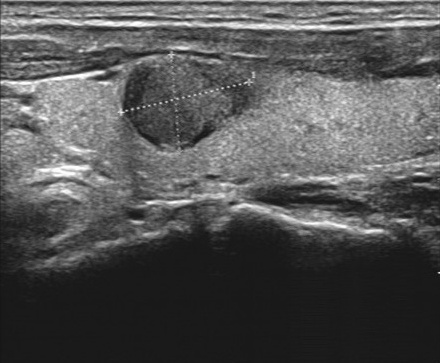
Still image from a thyroid ultrasound examination.
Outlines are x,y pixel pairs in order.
A focal thyroid nodule is seen at [118,113,129,135,142,148,155,155,173,155,193,149,244,116,261,117,267,84,250,76,237,59,224,54,215,58,157,53,139,58,130,66,121,89]. Malignant on needle biopsy.